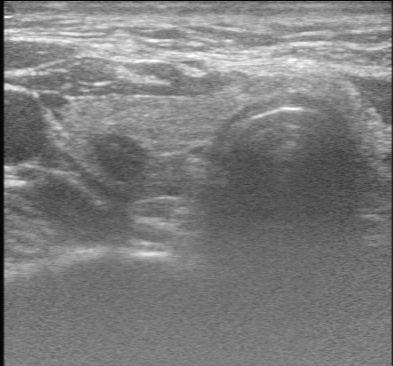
Thyroid sonogram, B-mode.
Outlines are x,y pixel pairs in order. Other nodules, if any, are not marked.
Finding: There is a thyroid nodule at [100,137,94,144,95,159,102,168,116,179,136,177,147,160,141,143,130,136,110,135].
Biopsy outcome: benign.